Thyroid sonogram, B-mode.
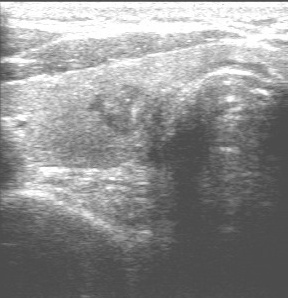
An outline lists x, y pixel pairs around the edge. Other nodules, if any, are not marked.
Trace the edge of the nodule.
[79, 109, 92, 113, 98, 125, 112, 135, 129, 138, 155, 132, 174, 115, 171, 101, 131, 83, 102, 76, 90, 79, 87, 87, 91, 93, 90, 98]
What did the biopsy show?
Malignant.